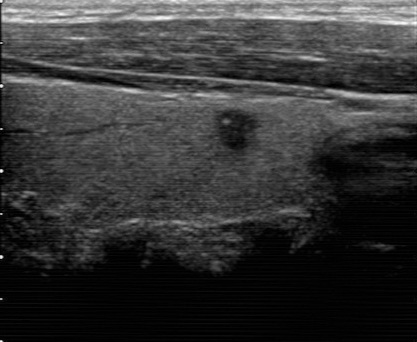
Still image from a thyroid ultrasound examination.
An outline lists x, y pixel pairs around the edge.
Ultrasound: Thyroid nodule: [221, 109, 214, 117, 217, 135, 230, 147, 248, 148, 259, 141, 256, 132, 262, 124, 254, 112, 238, 106].
Biopsy: malignant.